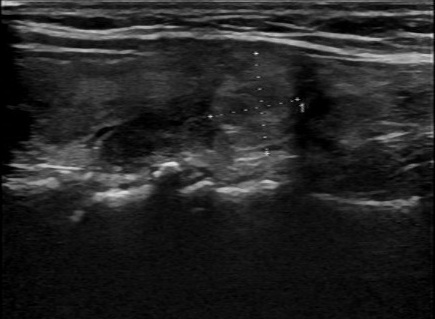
B-mode ultrasound of the thyroid.
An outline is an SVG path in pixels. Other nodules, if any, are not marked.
Biopsy-proven malignant nodule at M261 52L238 61L226 73L214 93L212 117L220 131L233 145L244 150L265 153L286 148L298 136L302 119V102L298 81L293 71L275 54Z.